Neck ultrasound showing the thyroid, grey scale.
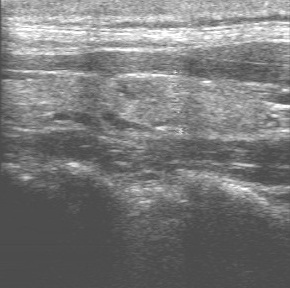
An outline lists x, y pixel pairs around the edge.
Benign nodule (needle biopsy): [95, 100, 99, 111, 124, 122, 165, 124, 181, 115, 190, 102, 190, 90, 183, 81, 175, 76, 127, 73, 114, 77, 102, 85].